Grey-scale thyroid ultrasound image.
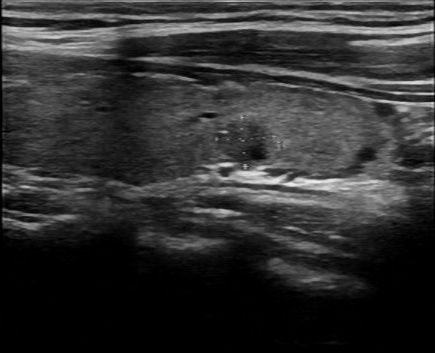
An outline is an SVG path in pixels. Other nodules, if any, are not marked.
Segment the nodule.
M213 132L214 140L218 150L227 161L236 165H253L265 162L277 154L278 143L274 132L269 125L258 116L233 115L219 122Z
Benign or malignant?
Malignant.